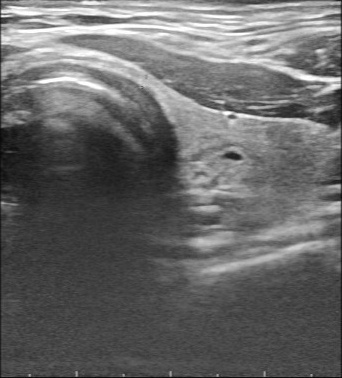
Neck ultrasound showing the thyroid, grey scale.
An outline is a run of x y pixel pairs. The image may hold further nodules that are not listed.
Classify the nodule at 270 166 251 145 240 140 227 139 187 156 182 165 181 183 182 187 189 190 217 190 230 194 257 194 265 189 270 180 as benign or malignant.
Cytology from needle biopsy was malignant.